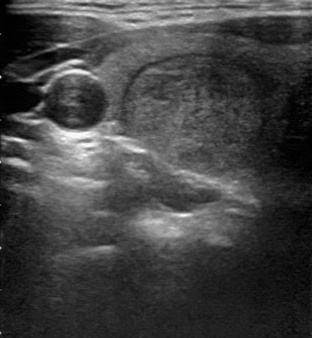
B-mode ultrasound of the thyroid.
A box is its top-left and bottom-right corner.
Finding: A focal thyroid nodule is seen at (123, 57), (272, 172).
Biopsy outcome: benign.